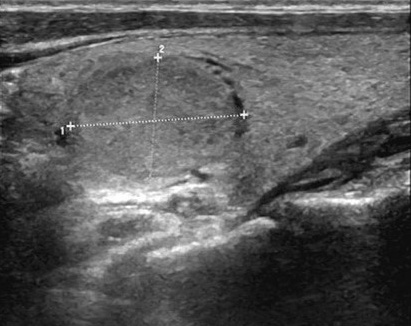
B-mode thyroid ultrasound.
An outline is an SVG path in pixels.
nodule: M256 178V149L242 99L244 84L222 54L187 46L155 56L99 51L75 69L69 107L54 130L55 140L70 155L151 193L209 182L241 185Z
biopsy: benign